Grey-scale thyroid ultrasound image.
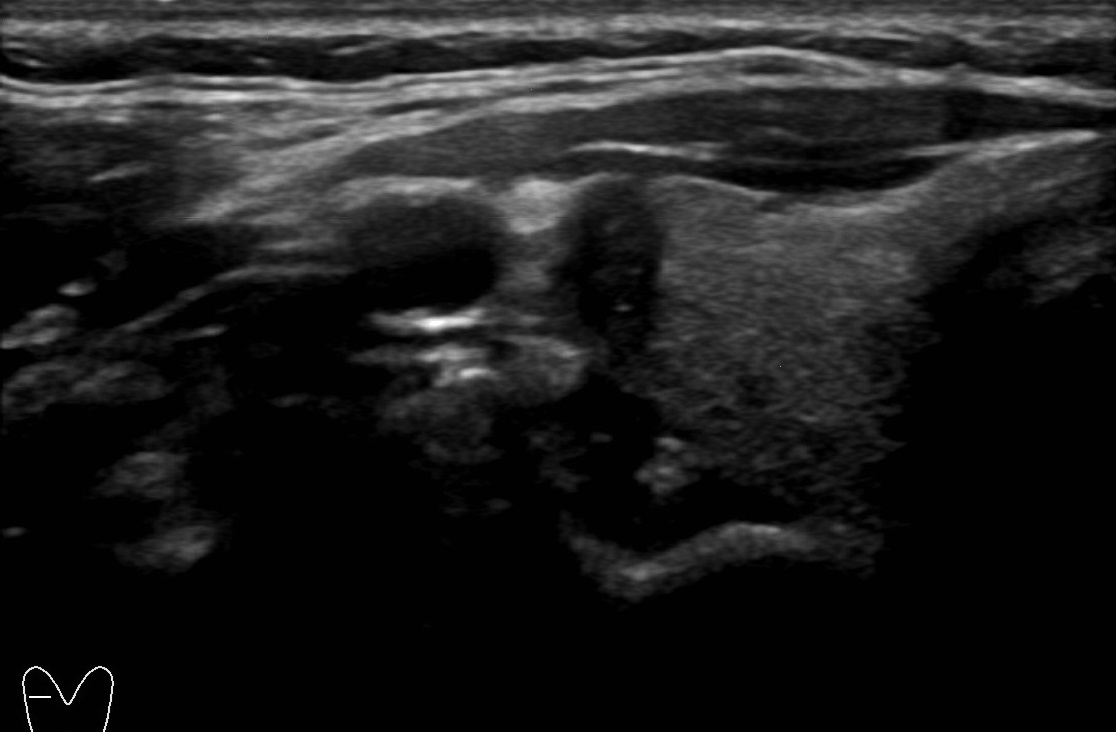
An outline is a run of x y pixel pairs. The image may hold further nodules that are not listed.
A thyroid nodule, malignant on biopsy, at 600 175 578 191 553 225 547 273 575 331 612 355 636 355 655 325 655 277 670 262 677 240 654 195 655 178 628 173.